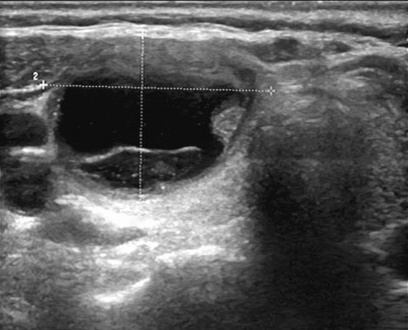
Grey-scale thyroid ultrasound image.
Calipers have been placed.
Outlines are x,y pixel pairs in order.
Ultrasound: A focal thyroid nodule is seen at [216,45,116,38,99,45,64,70,46,100,54,155,78,185,107,198,145,202,194,183,227,155,255,103,256,69].
Biopsy: benign.